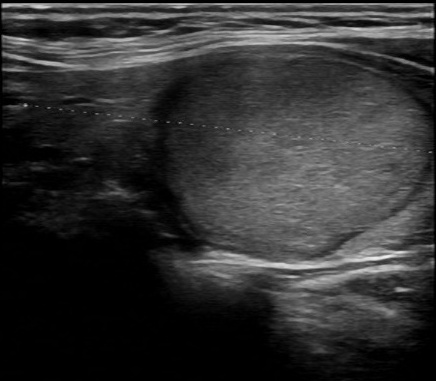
Neck ultrasound showing the thyroid, grey scale.
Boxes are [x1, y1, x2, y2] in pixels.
Ultrasound: Thyroid nodule: [152, 50, 433, 259]. It spans about two thirds of the image width.
Biopsy: benign.